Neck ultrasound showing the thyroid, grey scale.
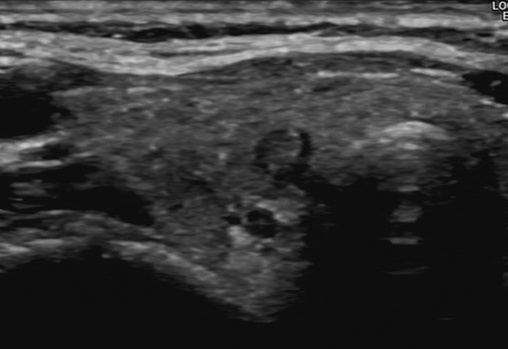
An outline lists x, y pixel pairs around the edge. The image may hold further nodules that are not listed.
{"nodules": [{"outline": [309, 130, 292, 126, 264, 131, 254, 138, 253, 152, 247, 169, 276, 189, 292, 186, 299, 177, 310, 168, 318, 148, 316, 141]}], "biopsy": "malignant"}